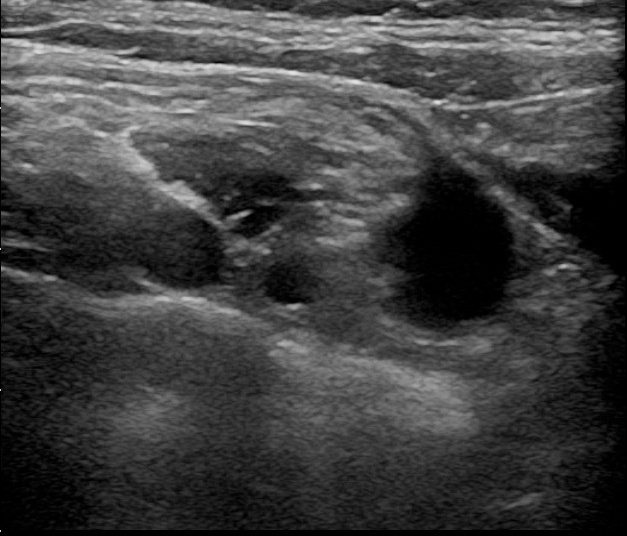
Thyroid sonogram, B-mode.
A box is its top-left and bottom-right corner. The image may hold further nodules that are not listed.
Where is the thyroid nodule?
(0, 90), (523, 347)
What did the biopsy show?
Needle biopsy: benign.